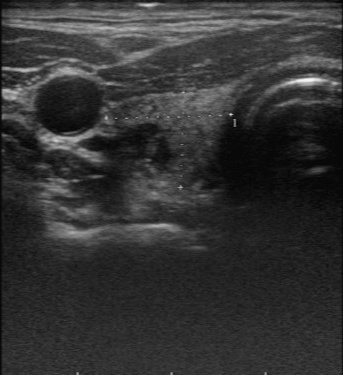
Still image from a thyroid ultrasound examination.
Calipers are visible.
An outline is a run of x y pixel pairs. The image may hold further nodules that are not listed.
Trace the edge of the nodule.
109 147 112 155 122 160 144 161 163 168 169 166 172 159 168 136 158 125 142 125 134 132 120 137
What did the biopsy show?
Malignant.